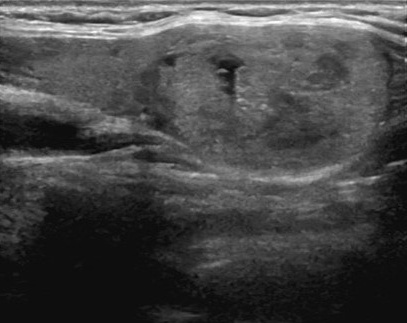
Neck ultrasound showing the thyroid, grey scale.
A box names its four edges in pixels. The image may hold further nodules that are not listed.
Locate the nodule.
left=132, top=28, right=391, bottom=178
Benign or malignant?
Benign.